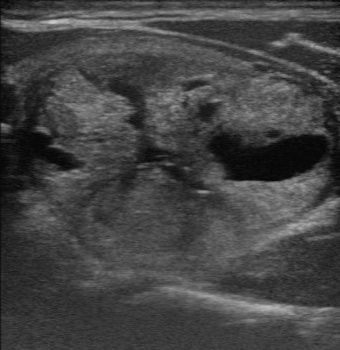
Grey-scale thyroid ultrasound image.
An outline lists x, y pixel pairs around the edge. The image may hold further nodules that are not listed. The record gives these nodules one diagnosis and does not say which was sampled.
{"nodules": [{"outline": [118, 69, 63, 76, 32, 96, 28, 135, 37, 164, 53, 178, 130, 170, 152, 146, 153, 119, 144, 91]}, {"outline": [196, 190, 150, 161, 95, 184, 82, 201, 77, 230, 112, 254, 183, 248, 202, 231, 205, 214]}, {"outline": [151, 95, 163, 155, 190, 185, 263, 195, 308, 185, 336, 165, 338, 134, 315, 87, 257, 61, 197, 57, 180, 64]}], "recorded_diagnosis": "benign"}